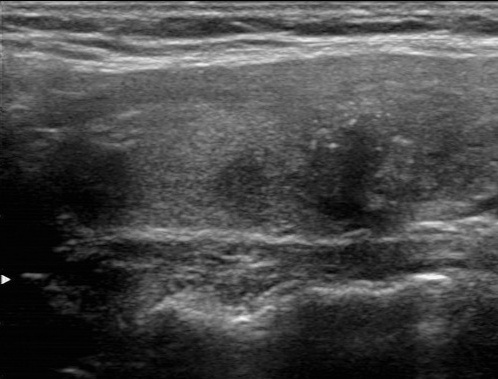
B-mode ultrasound of the thyroid.
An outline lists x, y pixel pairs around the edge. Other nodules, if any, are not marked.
{"nodules": [{"outline": [496, 84, 466, 71, 446, 80, 341, 84, 314, 109, 302, 105, 251, 136, 190, 199, 250, 230, 307, 242, 391, 241, 424, 221, 498, 217]}], "biopsy": "malignant"}